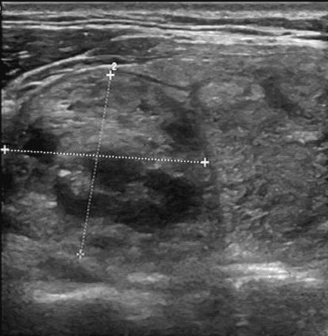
B-mode thyroid ultrasound.
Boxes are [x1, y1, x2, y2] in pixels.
Thyroid nodule: [3, 67, 226, 270]. It spans about two thirds of the image width. Needle biopsy: benign.